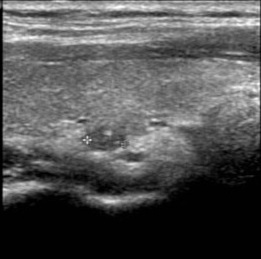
B-mode ultrasound of the thyroid.
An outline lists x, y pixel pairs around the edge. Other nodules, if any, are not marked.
{"nodules": [{"outline": [78, 137, 88, 150, 108, 153, 119, 150, 124, 145, 125, 141, 123, 131, 116, 127, 107, 125, 98, 125, 85, 130]}], "biopsy": "malignant"}